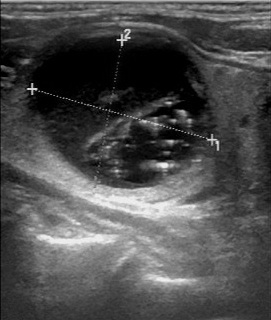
Still image from a thyroid ultrasound examination.
Calipers have been placed.
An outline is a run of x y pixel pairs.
Thyroid nodule: 28 55 18 104 46 157 73 176 103 188 147 192 190 181 211 159 218 142 218 119 208 75 198 55 175 35 141 22 84 21 56 32. It spans about three quarters of the image width. It was benign on biopsy.